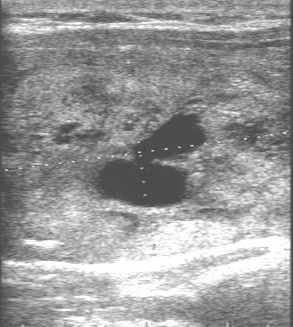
Neck ultrasound showing the thyroid, grey scale.
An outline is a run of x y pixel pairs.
Biopsy-proven benign nodule at 16 86 0 122 0 199 23 230 108 255 156 253 228 229 261 191 275 149 275 111 261 83 199 62 87 59 41 68.